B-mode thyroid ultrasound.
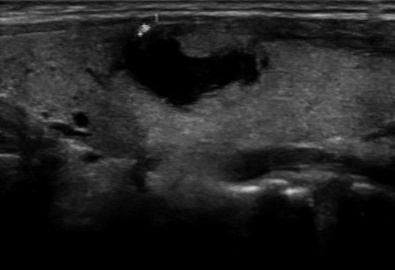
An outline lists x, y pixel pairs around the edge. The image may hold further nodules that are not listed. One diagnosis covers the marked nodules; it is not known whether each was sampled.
{"nodules": [{"outline": [84, 71, 106, 93, 118, 74, 156, 101, 191, 116, 190, 109, 214, 91, 262, 85, 274, 61, 258, 35, 244, 44, 231, 40, 209, 56, 185, 54, 177, 41, 200, 34, 203, 27, 142, 23, 100, 39, 109, 52, 107, 70, 89, 67], "may_hold_touching_nodules": true}], "recorded_diagnosis": "benign"}